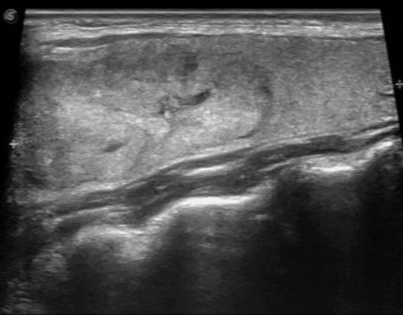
Thyroid sonogram, B-mode.
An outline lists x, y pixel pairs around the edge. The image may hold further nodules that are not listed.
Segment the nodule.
[276, 74, 241, 52, 180, 41, 111, 39, 75, 49, 67, 62, 49, 59, 32, 67, 22, 83, 7, 157, 8, 190, 58, 194, 90, 183, 126, 183, 190, 157, 254, 147, 275, 110, 271, 88]
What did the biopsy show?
It was benign on biopsy.